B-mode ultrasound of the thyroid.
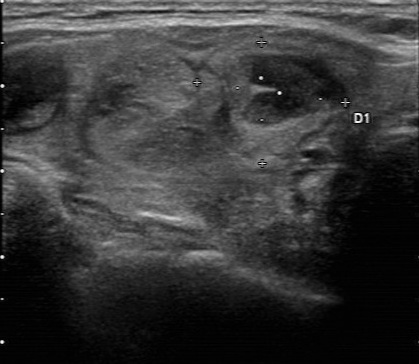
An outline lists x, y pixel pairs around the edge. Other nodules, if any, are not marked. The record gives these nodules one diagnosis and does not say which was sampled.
A lobed area that may be several touching nodules is marked at [346, 87, 324, 52, 292, 39, 228, 46, 211, 68, 200, 71, 168, 46, 137, 45, 104, 58, 90, 72, 73, 107, 73, 126, 89, 153, 134, 175, 177, 172, 220, 141, 251, 162, 280, 166, 307, 157, 334, 131, 347, 106]. One diagnosis is recorded for this image: benign.